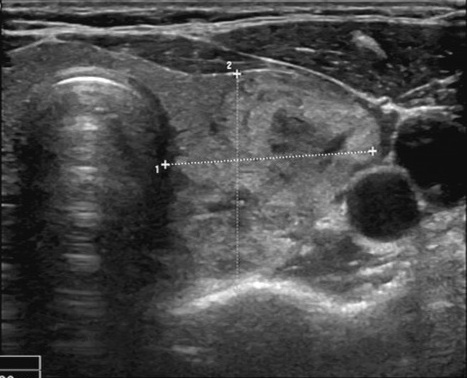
B-mode ultrasound of the thyroid.
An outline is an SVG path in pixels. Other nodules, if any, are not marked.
A nodule is marked at M353 99L278 75L240 73L216 84L195 106L177 137L167 180L181 231L208 266L221 277H253L281 267L375 150L370 115Z. It was benign on biopsy.